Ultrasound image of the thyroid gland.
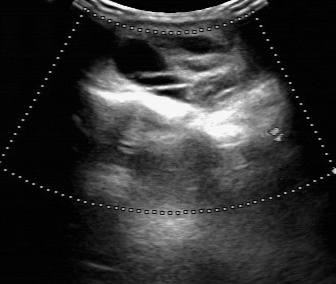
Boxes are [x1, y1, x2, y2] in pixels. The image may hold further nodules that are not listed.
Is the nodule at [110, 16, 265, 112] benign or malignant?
Benign.